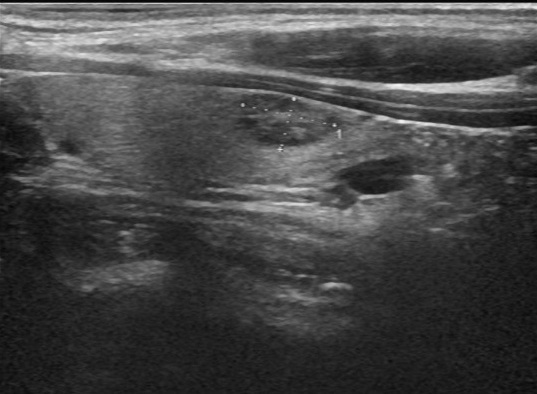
Still image from a thyroid ultrasound examination.
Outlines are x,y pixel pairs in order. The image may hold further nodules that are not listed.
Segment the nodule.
[238,107,241,131,244,137,256,145,270,148,319,145,332,135,342,131,348,122,336,113,284,93,242,96]
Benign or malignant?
Benign.